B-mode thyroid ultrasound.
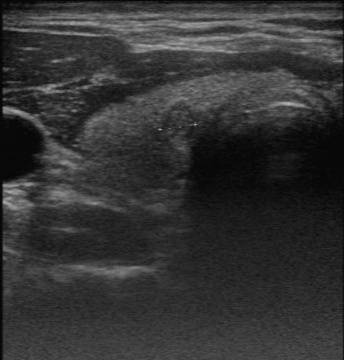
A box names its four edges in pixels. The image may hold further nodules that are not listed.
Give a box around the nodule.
left=162, top=99, right=196, bottom=151
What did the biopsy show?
Malignant.